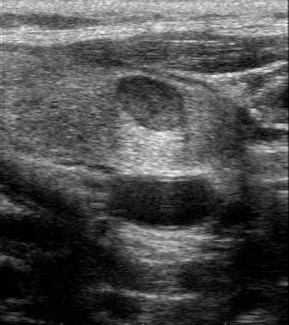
B-mode thyroid ultrasound.
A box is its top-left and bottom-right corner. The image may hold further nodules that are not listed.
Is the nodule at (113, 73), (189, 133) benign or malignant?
Malignant on needle biopsy.